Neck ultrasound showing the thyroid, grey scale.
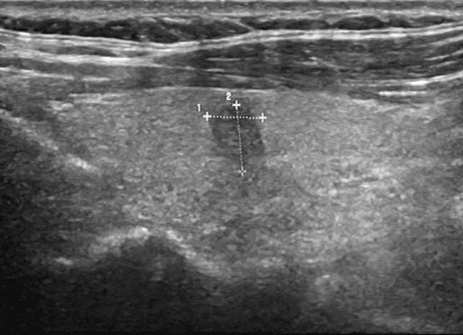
Calipers have been placed.
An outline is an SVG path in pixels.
Thyroid nodule: M213 103L208 107L205 116V132L209 147L215 154L221 156L238 175L250 181L260 179L267 167L266 151L258 123L250 107L239 101L228 99Z. It spans about an eighth of the image width. Biopsy result: malignant.